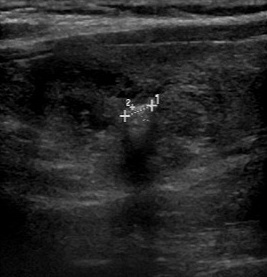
Neck ultrasound showing the thyroid, grey scale.
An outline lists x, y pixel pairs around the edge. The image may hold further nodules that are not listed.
{"nodules": [{"outline": [133, 98, 128, 101, 125, 106, 125, 121, 132, 126, 142, 127, 151, 119, 153, 105, 148, 101, 138, 101]}], "recorded_diagnosis": "benign"}